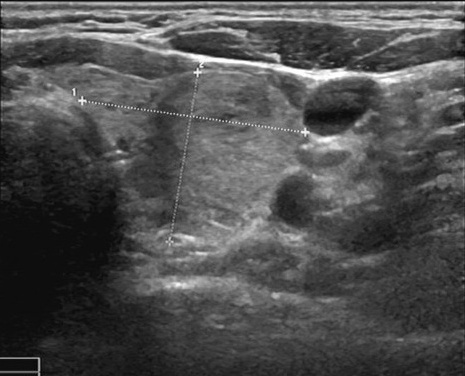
Thyroid sonogram, B-mode.
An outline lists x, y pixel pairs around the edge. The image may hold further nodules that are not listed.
{"nodules": [{"outline": [265, 74, 194, 71, 174, 82, 154, 102, 135, 136, 125, 189, 144, 227, 157, 238, 181, 243, 217, 239, 248, 223, 282, 179, 304, 142, 304, 125, 289, 98]}], "biopsy": "benign"}